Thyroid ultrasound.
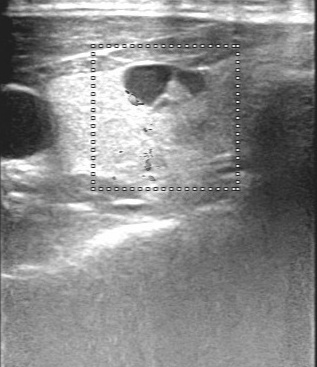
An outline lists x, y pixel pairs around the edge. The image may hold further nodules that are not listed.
{"nodules": [{"outline": [122, 73, 123, 83, 132, 98, 142, 104, 175, 105, 183, 103, 194, 98, 202, 87, 202, 76, 193, 70, 185, 70, 170, 64, 124, 67]}], "biopsy": "benign"}